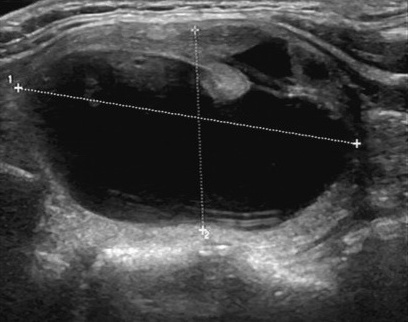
Thyroid sonogram, B-mode.
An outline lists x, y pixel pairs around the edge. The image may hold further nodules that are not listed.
{"nodules": [{"outline": [355, 91, 323, 51, 272, 34, 213, 55, 88, 47, 27, 73, 20, 85, 77, 208, 133, 226, 234, 230, 282, 224, 327, 196, 359, 149]}], "biopsy": "benign"}